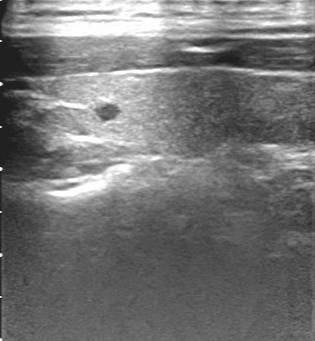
B-mode thyroid ultrasound.
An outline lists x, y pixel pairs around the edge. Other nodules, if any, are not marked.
A focal thyroid nodule is seen at [116, 102, 108, 102, 102, 106, 92, 107, 94, 113, 100, 118, 102, 124, 125, 113]. It is recorded as malignant.